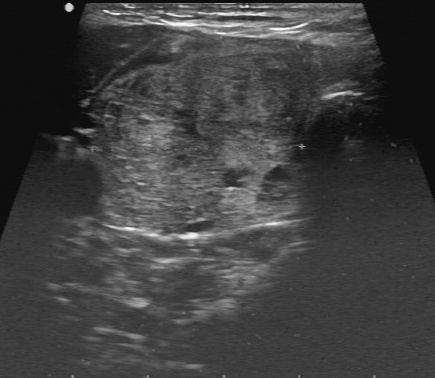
Thyroid sonogram, B-mode.
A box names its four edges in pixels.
Ultrasound: The nodule is at left=86, top=65, right=301, bottom=203.
Biopsy: benign.